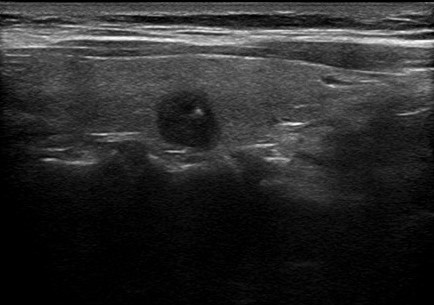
Grey-scale thyroid ultrasound image.
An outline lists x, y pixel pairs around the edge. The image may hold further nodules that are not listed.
{"nodules": [{"outline": [154, 104, 158, 129, 164, 141, 198, 151, 215, 148, 220, 138, 220, 127, 213, 103, 205, 88, 173, 90, 161, 97]}], "biopsy": "benign"}